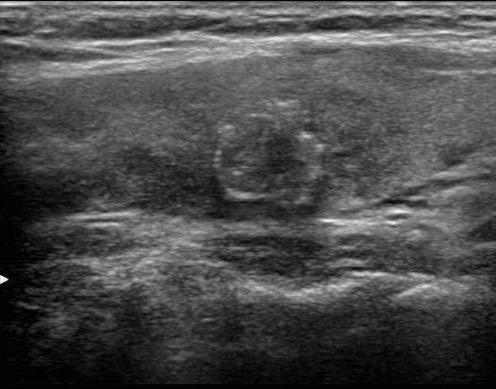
Thyroid sonogram, B-mode.
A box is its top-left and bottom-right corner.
Finding: There is a thyroid nodule at (209, 94), (327, 210).
Biopsy outcome: malignant.